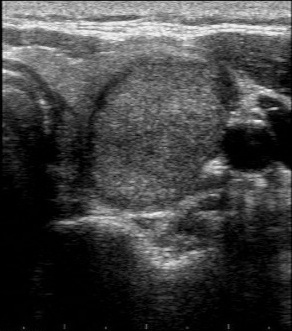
Thyroid sonogram, B-mode.
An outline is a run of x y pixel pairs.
nodule: 228 64 214 57 153 49 114 67 93 93 84 117 78 177 85 199 111 212 144 216 174 208 189 197 218 192 230 180 232 170 227 156 218 150 241 101 239 80
biopsy: malignant